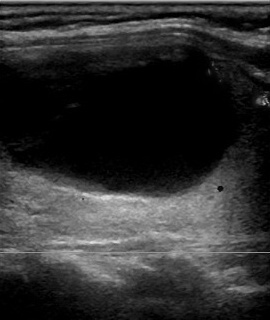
B-mode thyroid ultrasound.
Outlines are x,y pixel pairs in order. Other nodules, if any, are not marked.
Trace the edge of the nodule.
[234,81,211,51,191,42,11,50,0,56,0,153,11,172,36,174,82,192,129,201,181,195,212,175,242,134]
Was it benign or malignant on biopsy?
Benign.